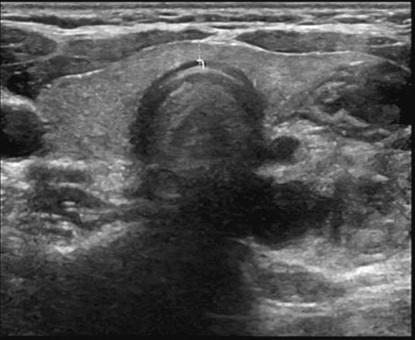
Neck ultrasound showing the thyroid, grey scale.
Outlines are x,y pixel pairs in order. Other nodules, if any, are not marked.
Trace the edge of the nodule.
[318,79,314,92,316,106,328,122,378,140,401,130,407,118,408,90,407,80,396,69,382,65,354,66,334,71]
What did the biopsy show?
Benign.